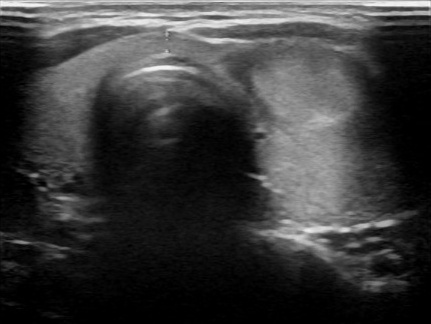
Neck ultrasound showing the thyroid, grey scale.
Calipers are visible.
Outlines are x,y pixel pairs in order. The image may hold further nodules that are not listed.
Findings: There is a thyroid nodule at [218,58,230,88,251,105,290,122,320,128,355,121,370,114,384,89,364,54,327,40,266,41,235,47]. It spans about two fifths of the image width.
Cytology: benign.